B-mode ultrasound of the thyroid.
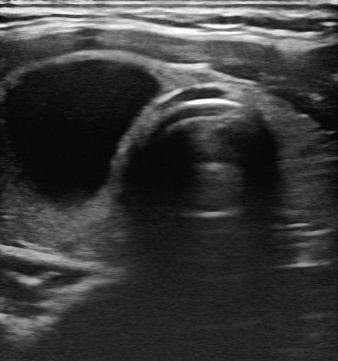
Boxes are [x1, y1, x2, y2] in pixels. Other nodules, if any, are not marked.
{"nodules": [{"box": [0, 57, 161, 205]}], "biopsy": "benign"}